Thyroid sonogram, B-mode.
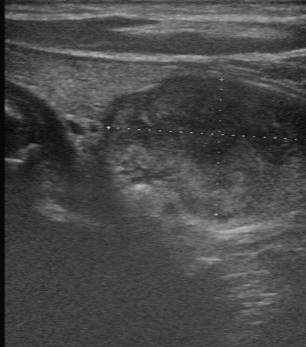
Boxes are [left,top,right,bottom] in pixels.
Benign nodule (needle biopsy): [106,75,306,229].